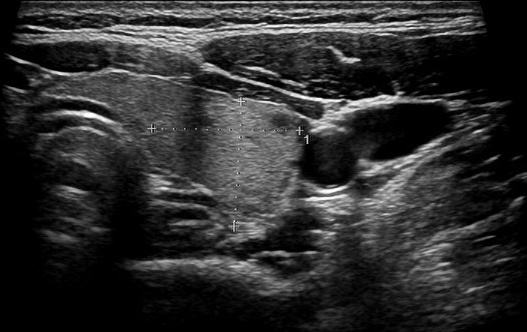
Neck ultrasound showing the thyroid, grey scale.
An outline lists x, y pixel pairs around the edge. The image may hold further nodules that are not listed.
{"nodules": [{"outline": [267, 117, 270, 125, 277, 131, 293, 132, 299, 130, 300, 123, 298, 116, 287, 110, 275, 110, 271, 112]}], "recorded_diagnosis": "benign"}